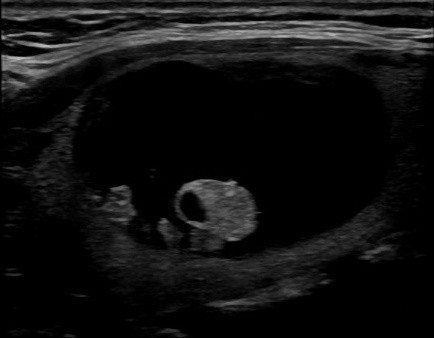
Grey-scale thyroid ultrasound image.
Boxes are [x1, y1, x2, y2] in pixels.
Findings: There is a thyroid nodule at [70, 61, 393, 262].
Cytology: benign.